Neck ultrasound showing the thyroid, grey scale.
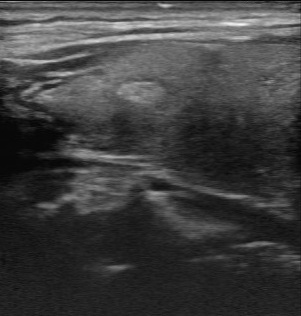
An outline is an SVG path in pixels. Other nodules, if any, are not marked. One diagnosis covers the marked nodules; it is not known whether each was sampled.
Two nodules are marked, from left to right: M102 81L101 94L108 103L114 107L138 110L158 109L167 107L171 100L169 91L164 84L153 76L114 75L107 76Z; M169 126L166 139L178 165L215 185L257 193L279 191L297 184L299 134L276 116L194 103L186 107Z. One diagnosis is recorded for this image: malignant.